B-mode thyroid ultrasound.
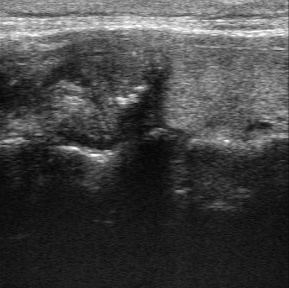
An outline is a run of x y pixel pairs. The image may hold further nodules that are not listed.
Thyroid nodule: 174 62 161 46 106 26 19 40 0 52 0 121 11 136 42 148 109 155 152 147 165 138 170 127. Its width is about three fifths of the image's.